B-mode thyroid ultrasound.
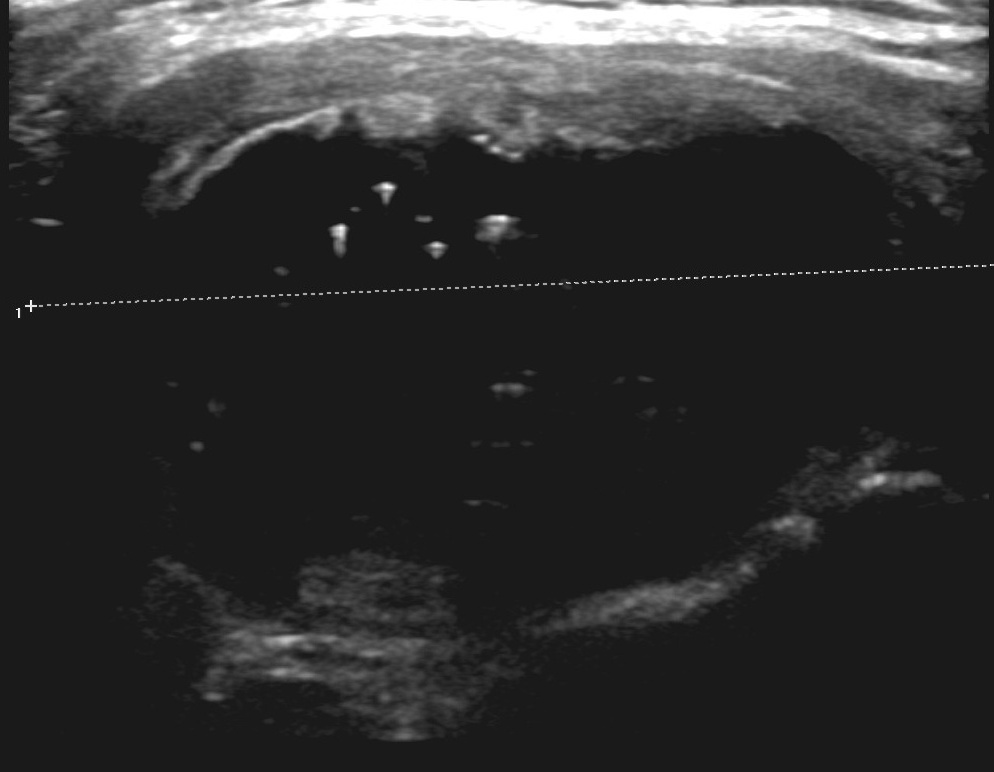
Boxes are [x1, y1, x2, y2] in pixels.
The nodule is at [35, 66, 994, 638]. It was benign on biopsy.